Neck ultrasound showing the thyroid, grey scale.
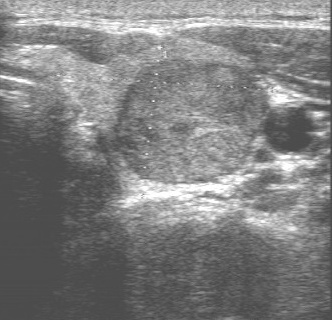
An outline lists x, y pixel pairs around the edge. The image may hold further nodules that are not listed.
{"nodules": [{"outline": [143, 69, 121, 103, 115, 128, 118, 159, 126, 170, 144, 180, 187, 184, 216, 179, 239, 167, 255, 142, 255, 93, 249, 76, 232, 64, 168, 60]}], "biopsy": "benign"}